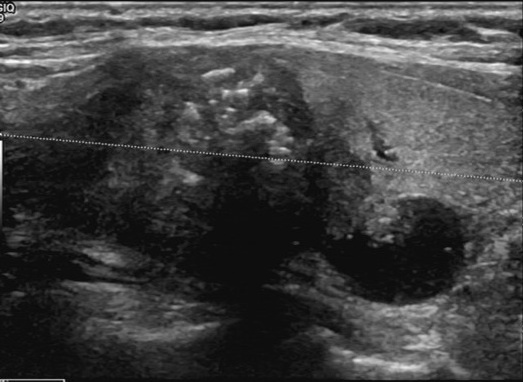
B-mode thyroid ultrasound.
Calipers have been placed.
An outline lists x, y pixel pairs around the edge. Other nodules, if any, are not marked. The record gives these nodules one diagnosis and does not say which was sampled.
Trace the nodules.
There are two marked nodules (left to right): [294, 74, 258, 58, 205, 58, 130, 77, 99, 108, 83, 137, 78, 176, 88, 216, 115, 234, 184, 245, 254, 230, 305, 205, 317, 190, 323, 166, 309, 104]; [327, 245, 332, 270, 348, 294, 376, 304, 422, 304, 445, 293, 462, 273, 470, 259, 472, 241, 467, 215, 455, 203, 422, 194, 377, 194, 354, 207].
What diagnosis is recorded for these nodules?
The diagnosis recorded for this image is malignant.